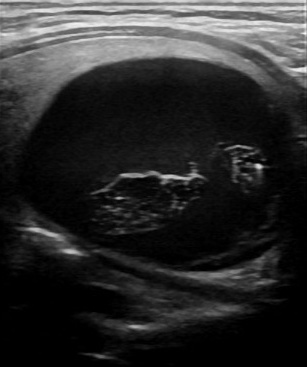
Thyroid sonogram, B-mode.
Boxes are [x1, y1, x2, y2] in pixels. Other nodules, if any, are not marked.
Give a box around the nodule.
[21, 55, 305, 271]
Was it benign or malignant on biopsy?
Benign.